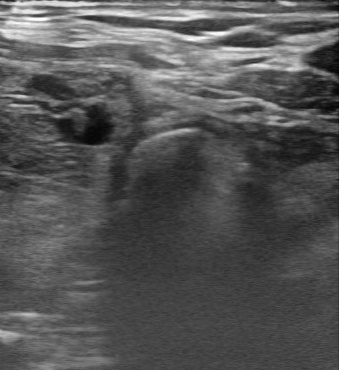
Grey-scale thyroid ultrasound image.
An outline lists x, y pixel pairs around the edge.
Thyroid nodule: [0, 73, 0, 161, 5, 165, 67, 182, 95, 185, 111, 176, 131, 154, 137, 109, 126, 74, 112, 68, 58, 63]. It spans about two fifths of the image width. Benign on needle biopsy.